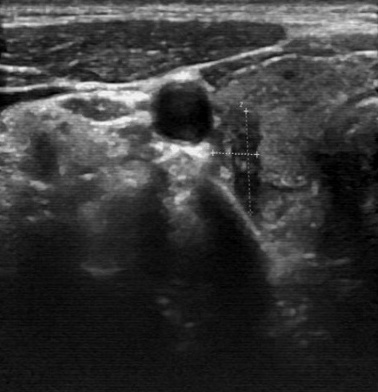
B-mode thyroid ultrasound.
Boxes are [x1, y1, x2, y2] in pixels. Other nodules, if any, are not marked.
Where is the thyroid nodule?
[229, 109, 263, 176]
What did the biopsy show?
Malignant.